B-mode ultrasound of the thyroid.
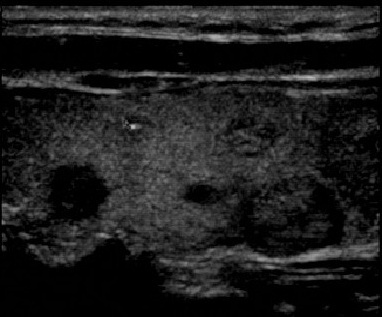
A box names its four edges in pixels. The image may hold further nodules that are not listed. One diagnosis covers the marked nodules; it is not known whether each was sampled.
Two nodules are marked, from left to right: left=45, top=161, right=106, bottom=224; left=239, top=175, right=346, bottom=256. One diagnosis is recorded for this image: benign.